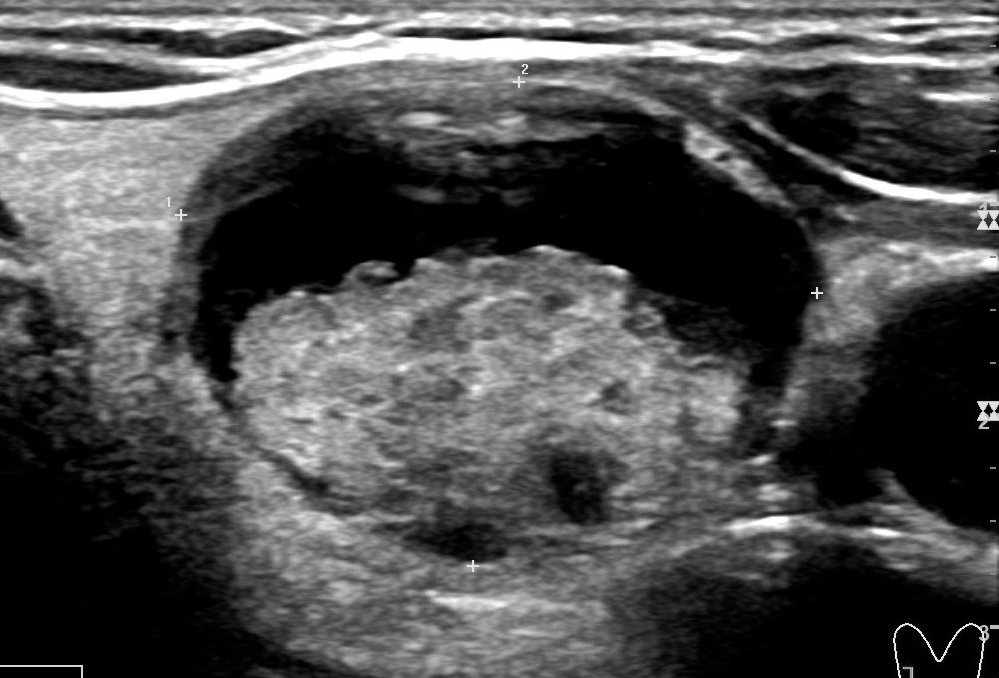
Still image from a thyroid ultrasound examination.
Calipers have been placed.
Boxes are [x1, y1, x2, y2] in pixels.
Benign nodule (needle biopsy): [144, 78, 831, 578].